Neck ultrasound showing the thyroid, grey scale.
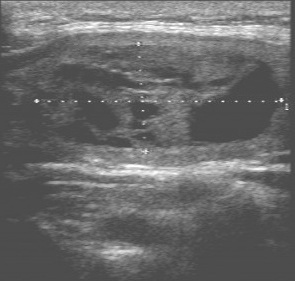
Calipers are visible.
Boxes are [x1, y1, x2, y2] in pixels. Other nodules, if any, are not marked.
Findings: A focal thyroid nodule is seen at [38, 42, 280, 149].
Cytology: benign.